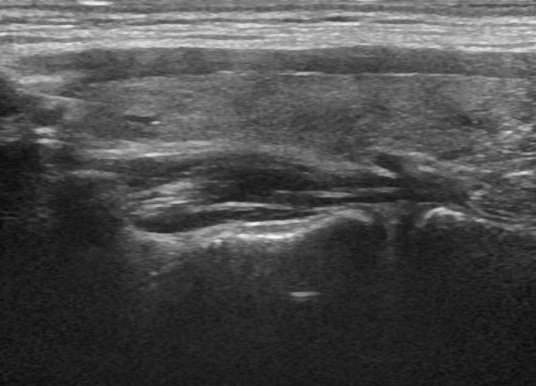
Neck ultrasound showing the thyroid, grey scale.
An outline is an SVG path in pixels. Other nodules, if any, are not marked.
Finding: The nodule is at M435 120L453 137H466L484 144L495 145L501 132L499 126L489 118L470 110L451 109L439 113Z.
Diagnosis on record: benign.